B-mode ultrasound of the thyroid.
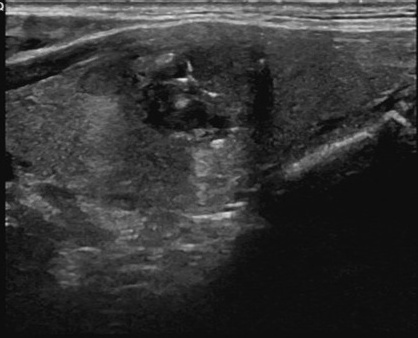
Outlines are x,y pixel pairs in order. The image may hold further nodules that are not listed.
A focal thyroid nodule is seen at [270,63,253,49,239,44,201,44,160,51,127,70,119,79,116,94,125,114,146,136,181,145,241,139,259,131,273,114]. Needle biopsy: benign.